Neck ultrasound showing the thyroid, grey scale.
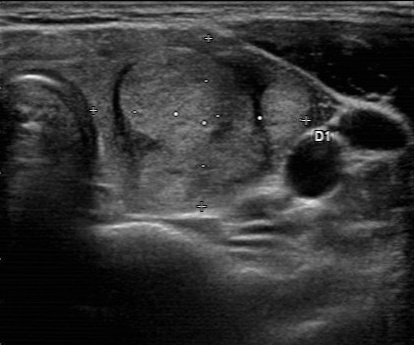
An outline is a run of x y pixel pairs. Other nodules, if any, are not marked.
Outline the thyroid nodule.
340 100 303 73 214 30 192 30 162 46 144 47 118 70 109 106 122 196 132 214 185 218 227 208 275 174 280 152 337 111
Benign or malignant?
Needle biopsy: benign.